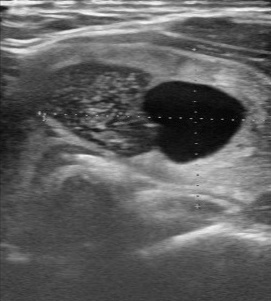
B-mode ultrasound of the thyroid.
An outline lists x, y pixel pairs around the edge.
Findings: A focal thyroid nodule is seen at [38, 81, 42, 106, 51, 117, 126, 160, 150, 153, 179, 165, 203, 159, 224, 149, 249, 115, 238, 98, 220, 87, 182, 78, 161, 79, 117, 61, 77, 60, 45, 71]. Its width is about three quarters of the image's.
Cytology: benign.